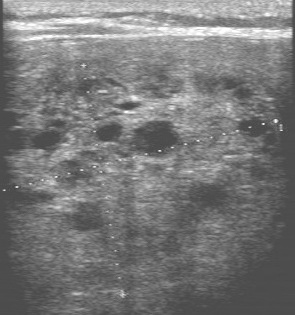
Grey-scale thyroid ultrasound image.
Calipers have been placed.
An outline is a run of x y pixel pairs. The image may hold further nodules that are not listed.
A nodule is marked at 12 114 4 239 15 274 31 287 88 296 168 286 237 258 276 222 286 182 281 121 269 98 245 77 193 61 104 59 42 82. Needle biopsy: benign.